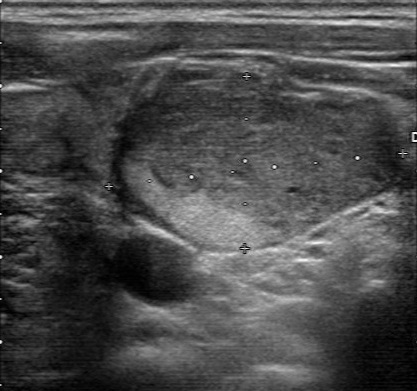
Thyroid sonogram, B-mode.
Calipers have been placed.
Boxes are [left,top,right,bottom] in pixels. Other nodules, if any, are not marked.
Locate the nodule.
[110,67,406,251]
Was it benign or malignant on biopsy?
Benign.